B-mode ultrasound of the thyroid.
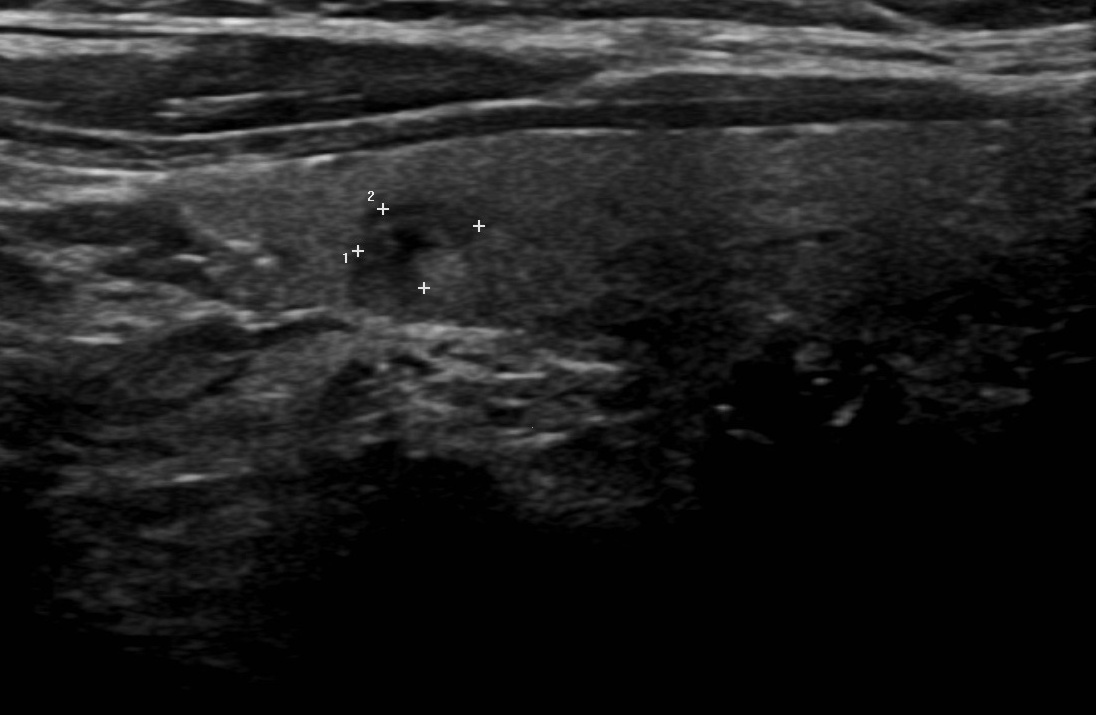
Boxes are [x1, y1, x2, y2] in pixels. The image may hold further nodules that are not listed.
There is a thyroid nodule at [343, 183, 568, 329]. Its width is about a fifth of the image's. Malignant on needle biopsy.